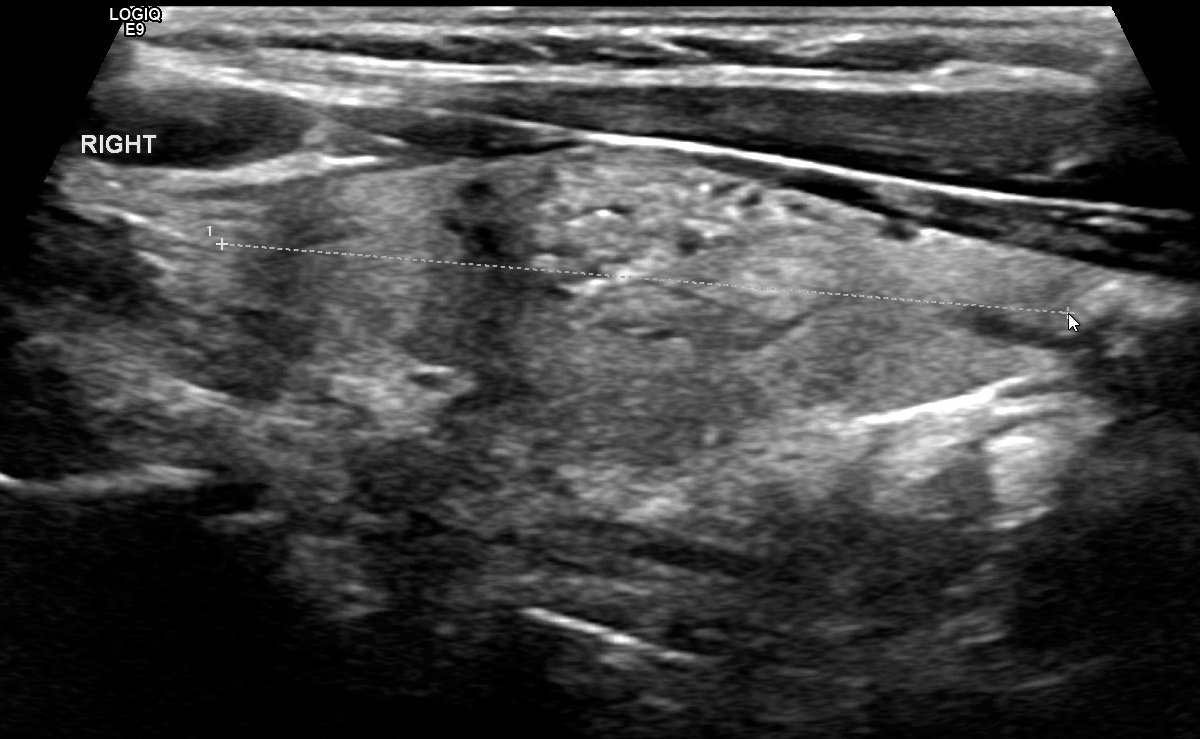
Thyroid sonogram, B-mode.
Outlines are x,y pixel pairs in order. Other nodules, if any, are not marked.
Ultrasound: Thyroid nodule: [525,211,528,273,572,328,736,363,783,351,843,302,850,267,843,223,757,182,549,157,554,182].
Biopsy: benign.